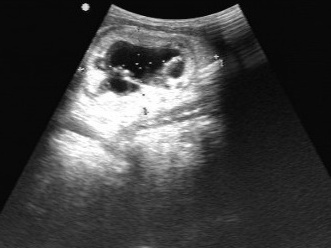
B-mode thyroid ultrasound.
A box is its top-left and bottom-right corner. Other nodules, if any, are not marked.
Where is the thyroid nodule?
(83, 26), (198, 103)
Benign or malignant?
Biopsy result: benign.